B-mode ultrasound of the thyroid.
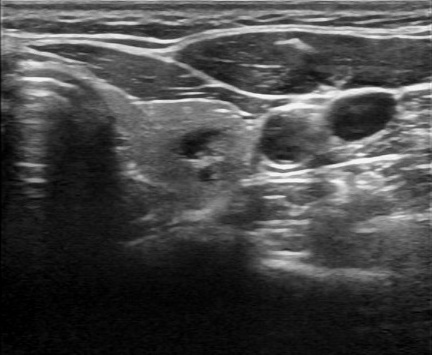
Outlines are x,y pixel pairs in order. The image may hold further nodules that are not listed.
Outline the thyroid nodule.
[237,121,224,124,213,120,200,126,188,128,167,142,167,148,173,160,184,168,200,187,218,196,231,187,241,175,245,136,244,128]
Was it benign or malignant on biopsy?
Malignant.